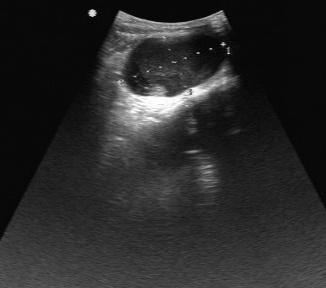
Neck ultrasound showing the thyroid, grey scale.
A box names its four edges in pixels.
Nodule: left=121, top=31, right=227, bottom=98
Biopsy result: benign